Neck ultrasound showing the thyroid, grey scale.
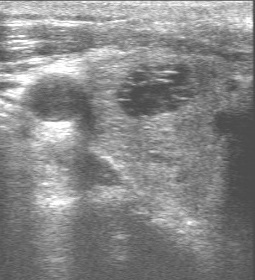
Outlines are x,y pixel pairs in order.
A thyroid nodule, benign on biopsy, at [123,72,118,85,118,102,123,109,139,117,165,117,179,110,188,100,189,85,187,77,176,62,164,60,135,61].